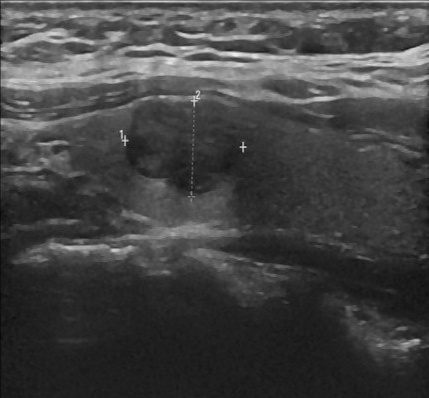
B-mode ultrasound of the thyroid.
The image carries calipers.
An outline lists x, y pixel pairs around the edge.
Thyroid nodule: [133, 112, 126, 128, 126, 152, 132, 168, 149, 185, 182, 200, 202, 200, 222, 195, 235, 185, 246, 159, 246, 135, 237, 115, 214, 102, 197, 99, 162, 99, 143, 104]. Biopsy result: malignant.